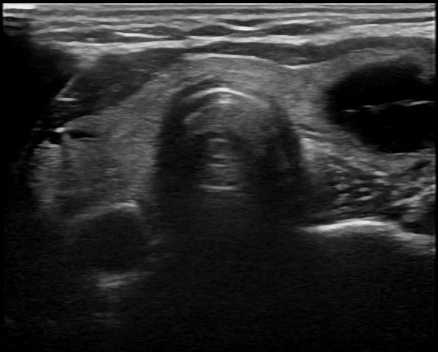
Neck ultrasound showing the thyroid, grey scale.
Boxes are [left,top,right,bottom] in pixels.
Location: [322,57,438,153]
Cytology: benign